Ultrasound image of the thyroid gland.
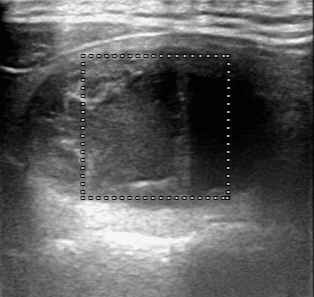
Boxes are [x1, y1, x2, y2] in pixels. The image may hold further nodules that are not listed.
{"nodules": [{"box": [16, 31, 288, 213]}], "biopsy": "benign"}